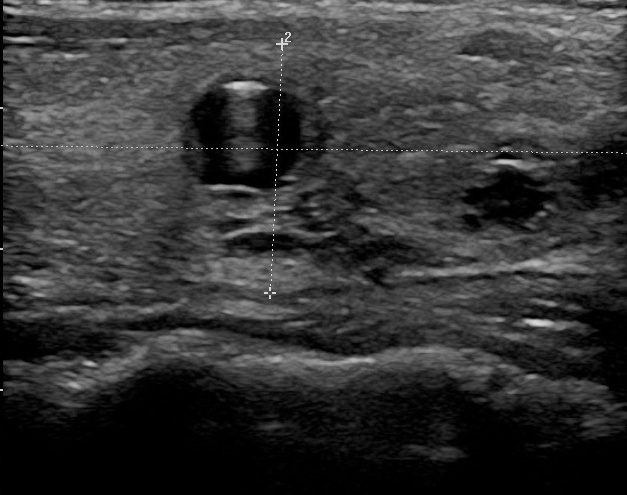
B-mode ultrasound of the thyroid.
Calipers have been placed.
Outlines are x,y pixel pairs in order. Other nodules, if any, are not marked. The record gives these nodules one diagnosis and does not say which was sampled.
nodule 1: [204,89,185,120,176,152,181,171,192,182,233,197,262,197,290,189,318,164,325,146,323,124,314,103,298,87,266,75,241,75]
nodule 2: [557,143,543,134,522,129,488,133,473,143,453,166,445,182,445,207,453,226,484,240,521,241,542,236,563,214,573,186,570,161]
diagnosis: benign (for the image as a whole)